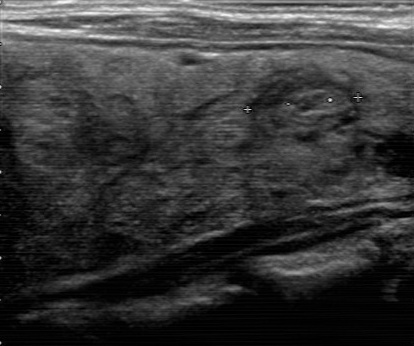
B-mode thyroid ultrasound.
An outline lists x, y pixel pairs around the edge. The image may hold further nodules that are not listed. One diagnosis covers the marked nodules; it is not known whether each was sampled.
{"nodules": [{"outline": [366, 105, 349, 83, 301, 70, 212, 100, 159, 143, 149, 114, 125, 94, 68, 114, 79, 163, 115, 171, 136, 161, 103, 189, 91, 224, 126, 244, 249, 215, 297, 195, 338, 191, 377, 171], "may_hold_touching_nodules": true}], "recorded_diagnosis": "benign"}